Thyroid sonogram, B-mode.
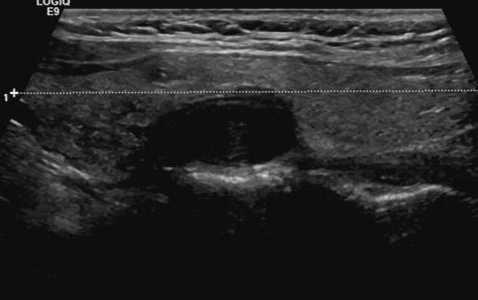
Calipers have been placed.
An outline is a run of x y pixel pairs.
Ultrasound: A nodule is marked at 316 147 303 127 297 107 277 93 276 85 247 85 175 106 140 127 131 122 117 126 142 141 113 169 133 174 193 164 212 168 259 166 295 153 315 153. It spans about two fifths of the image width.
Biopsy: benign.